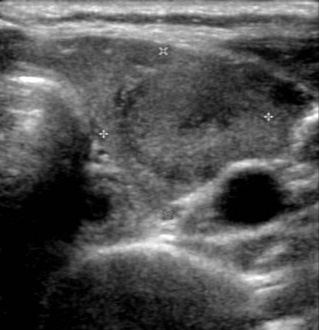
Neck ultrasound showing the thyroid, grey scale.
The image carries calipers.
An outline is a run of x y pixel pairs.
Location: 110 95 108 131 121 158 146 176 180 187 206 184 235 163 281 160 312 105 297 85 256 64 190 46 165 46 140 58
Cytology: benign